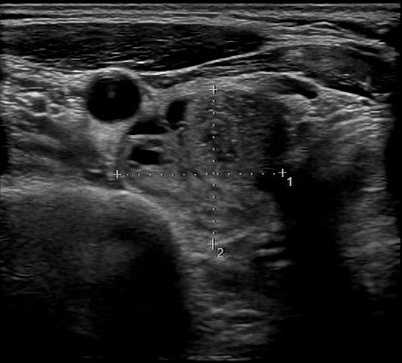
B-mode thyroid ultrasound.
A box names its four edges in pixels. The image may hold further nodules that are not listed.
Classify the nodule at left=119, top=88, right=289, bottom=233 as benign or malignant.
It was benign on biopsy.